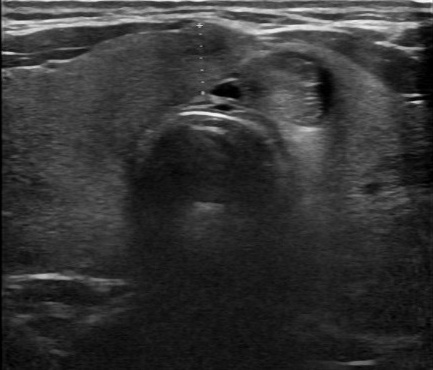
B-mode thyroid ultrasound.
The image carries calipers.
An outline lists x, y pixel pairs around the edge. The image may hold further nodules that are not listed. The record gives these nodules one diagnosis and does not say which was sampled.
Two nodules are marked, from left to right: [183, 30, 184, 50, 195, 54, 223, 52, 229, 45, 225, 32, 218, 28, 191, 27]; [204, 90, 202, 101, 236, 107, 290, 131, 313, 130, 327, 123, 336, 105, 337, 84, 330, 65, 318, 55, 299, 50, 270, 49, 252, 55]. One diagnosis is recorded for this image: benign.